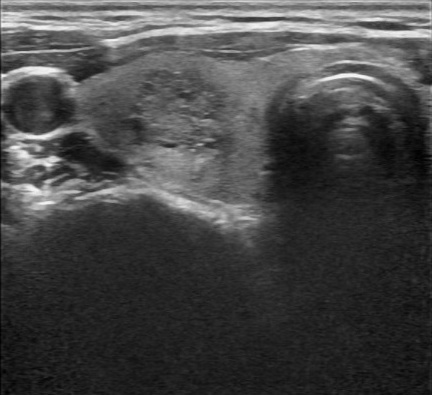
B-mode thyroid ultrasound.
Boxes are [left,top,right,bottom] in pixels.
A nodule is marked at [118,63,240,201]. Biopsy result: malignant.